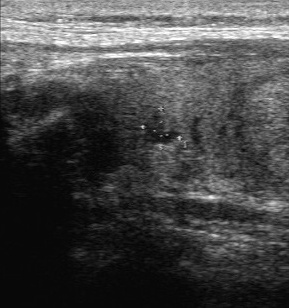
Still image from a thyroid ultrasound examination.
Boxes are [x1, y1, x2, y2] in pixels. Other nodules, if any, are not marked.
{"nodules": [{"box": [140, 105, 183, 146]}], "biopsy": "benign"}